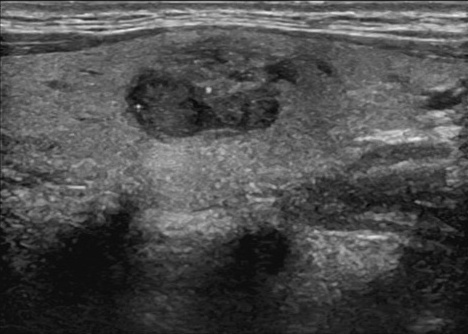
B-mode thyroid ultrasound.
Calipers have been placed.
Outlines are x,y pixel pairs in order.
Nodule: [302,75,290,54,258,40,224,34,161,44,132,73,125,86,121,113,135,129,163,143,210,143,272,129,283,111,283,92,277,84,281,81,300,88]
Biopsy result: malignant